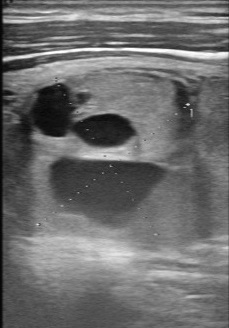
Still image from a thyroid ultrasound examination.
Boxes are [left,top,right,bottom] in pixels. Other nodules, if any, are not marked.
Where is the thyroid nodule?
[23,67,201,223]
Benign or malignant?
Benign on needle biopsy.